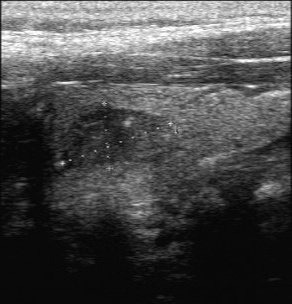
Grey-scale thyroid ultrasound image.
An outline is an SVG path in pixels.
Malignant nodule (needle biopsy): M57 138V173L109 174L119 171L149 175L159 171L168 161L174 147V129L166 114L122 103L94 101L72 113Z.